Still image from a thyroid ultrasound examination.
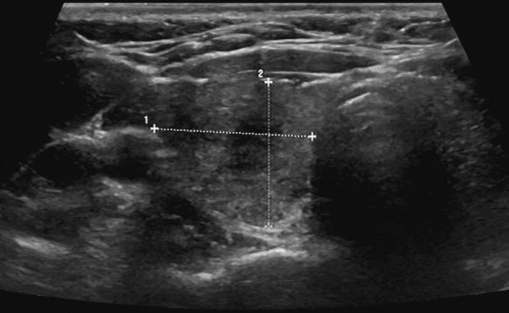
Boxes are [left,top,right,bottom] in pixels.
A nodule is marked at [158,76,301,224]. It was malignant on biopsy.